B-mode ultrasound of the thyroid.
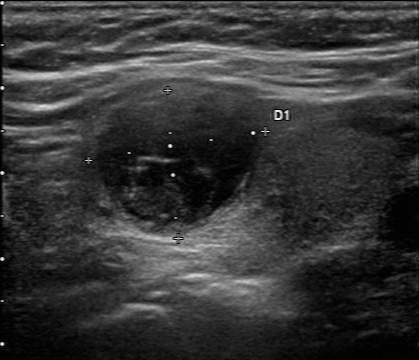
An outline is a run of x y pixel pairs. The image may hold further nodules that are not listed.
Findings: A focal thyroid nodule is seen at 261 119 211 95 183 87 107 104 85 125 86 169 99 192 122 219 159 240 192 233 230 210 255 183 268 139. It spans about two fifths of the image width.
Cytology: benign.